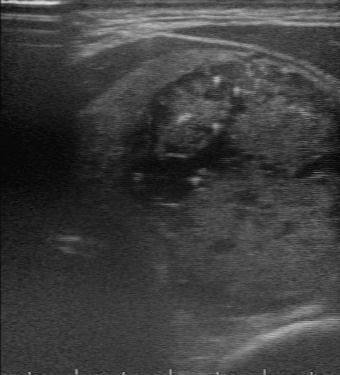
Thyroid sonogram, B-mode.
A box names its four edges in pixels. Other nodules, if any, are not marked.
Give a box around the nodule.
left=114, top=49, right=340, bottom=328
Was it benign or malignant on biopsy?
Malignant.